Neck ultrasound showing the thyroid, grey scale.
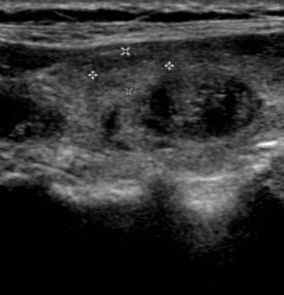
Calipers are visible.
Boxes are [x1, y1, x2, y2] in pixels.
Ultrasound: A nodule is marked at [88, 58, 272, 161].
Biopsy: benign.